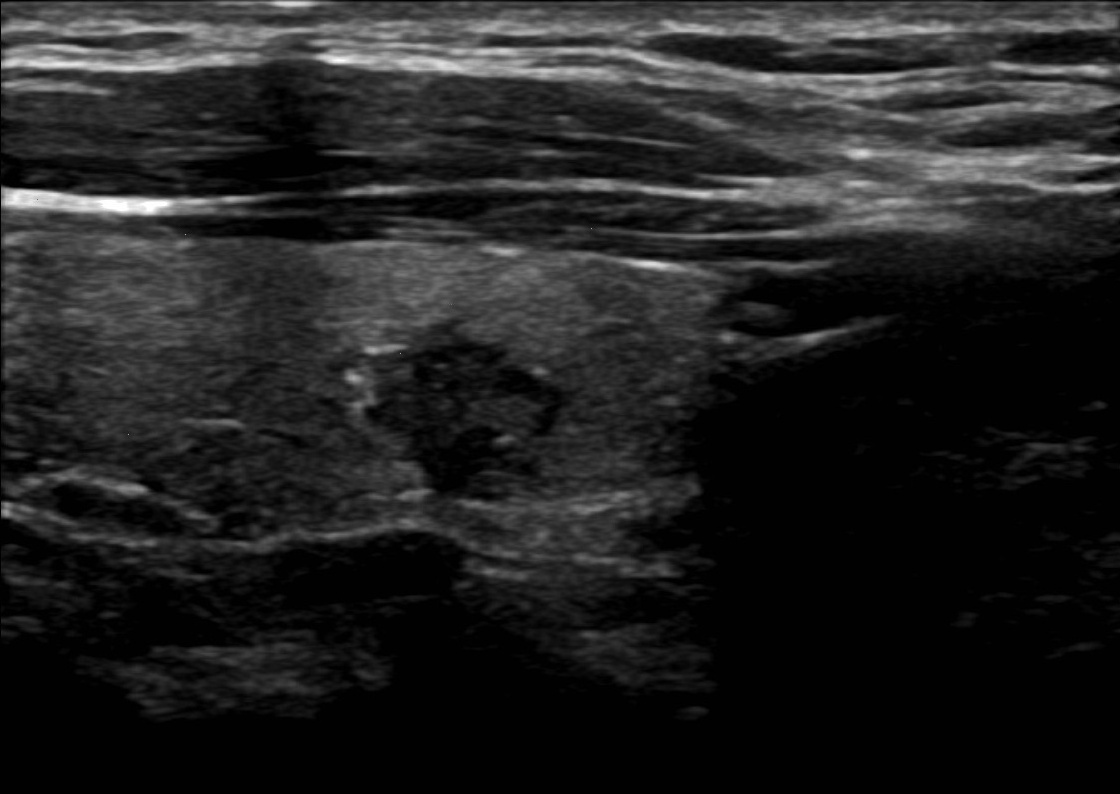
Neck ultrasound showing the thyroid, grey scale.
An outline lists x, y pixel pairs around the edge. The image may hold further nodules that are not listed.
{"nodules": [{"outline": [335, 359, 345, 418, 367, 446, 410, 465, 423, 480, 427, 504, 459, 495, 496, 504, 519, 502, 553, 465, 553, 435, 577, 413, 575, 397, 550, 387, 501, 341, 480, 339, 467, 322, 446, 316, 419, 318, 395, 333, 356, 339]}], "biopsy": "malignant"}